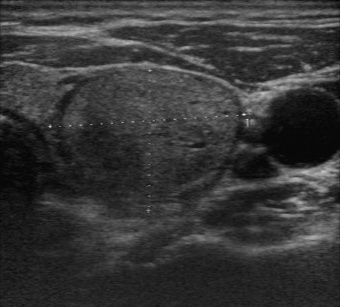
Neck ultrasound showing the thyroid, grey scale.
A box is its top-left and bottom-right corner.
nodule: (62, 68), (240, 199)
biopsy: benign